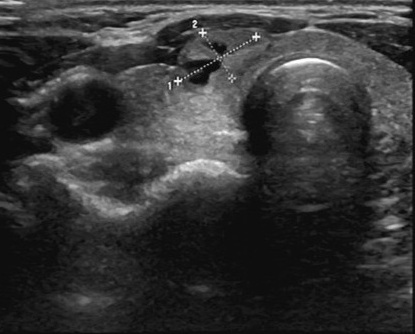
B-mode thyroid ultrasound.
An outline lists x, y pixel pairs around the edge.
Ultrasound: There is a thyroid nodule at [254, 34, 243, 28, 227, 26, 201, 31, 177, 55, 175, 80, 183, 89, 208, 90, 235, 83, 246, 75, 261, 59, 260, 44].
Biopsy: benign.